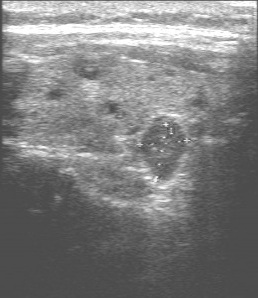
Grey-scale thyroid ultrasound image.
Calipers have been placed.
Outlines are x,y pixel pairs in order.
There is a thyroid nodule at [173,116,161,116,148,121,140,136,138,153,146,174,158,187,172,180,183,161,194,152,188,141,182,123]. Malignant on needle biopsy.